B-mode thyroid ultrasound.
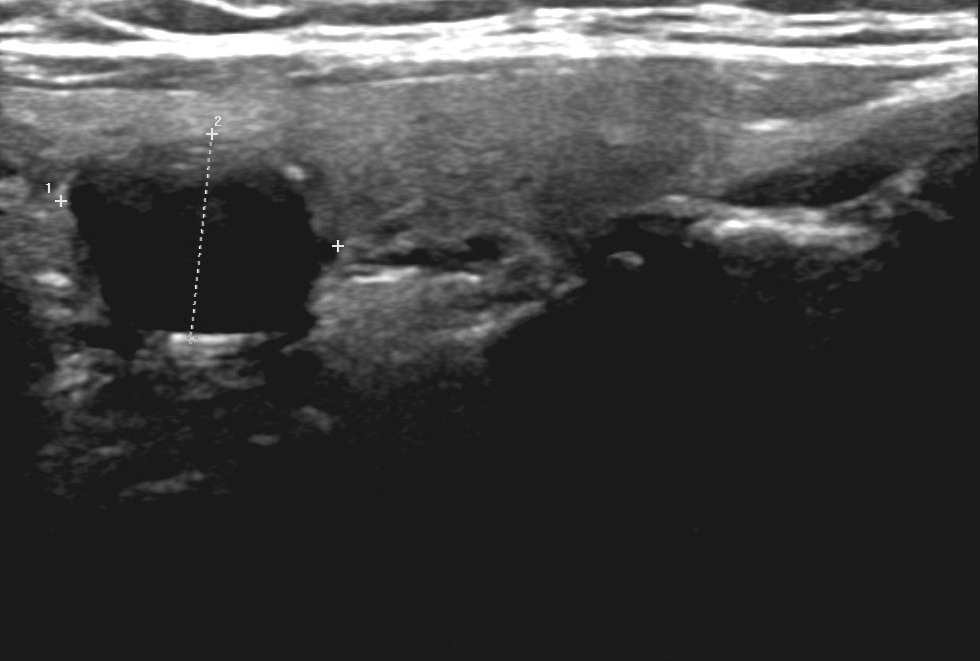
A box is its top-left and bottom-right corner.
Benign nodule (needle biopsy): (54, 132), (340, 347).